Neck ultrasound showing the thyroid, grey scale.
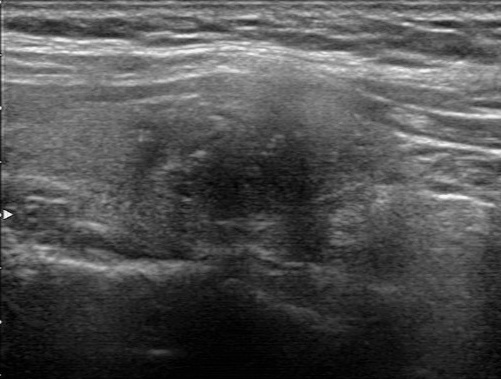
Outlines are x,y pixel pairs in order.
The nodule is at [138,147,137,170,143,186,170,219,187,229,230,228,298,212,315,197,324,181,314,151,290,133,203,102,167,109,144,133]. Biopsy result: malignant.